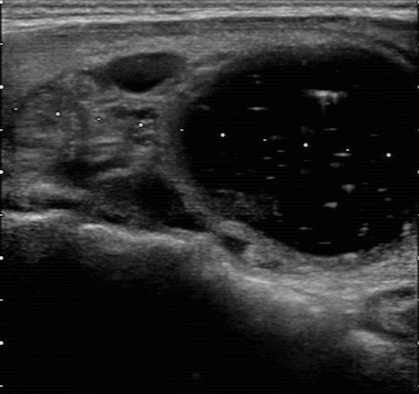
Grey-scale thyroid ultrasound image.
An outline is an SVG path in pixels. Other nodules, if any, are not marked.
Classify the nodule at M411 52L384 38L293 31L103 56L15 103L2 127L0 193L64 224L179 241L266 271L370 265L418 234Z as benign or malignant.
Benign.